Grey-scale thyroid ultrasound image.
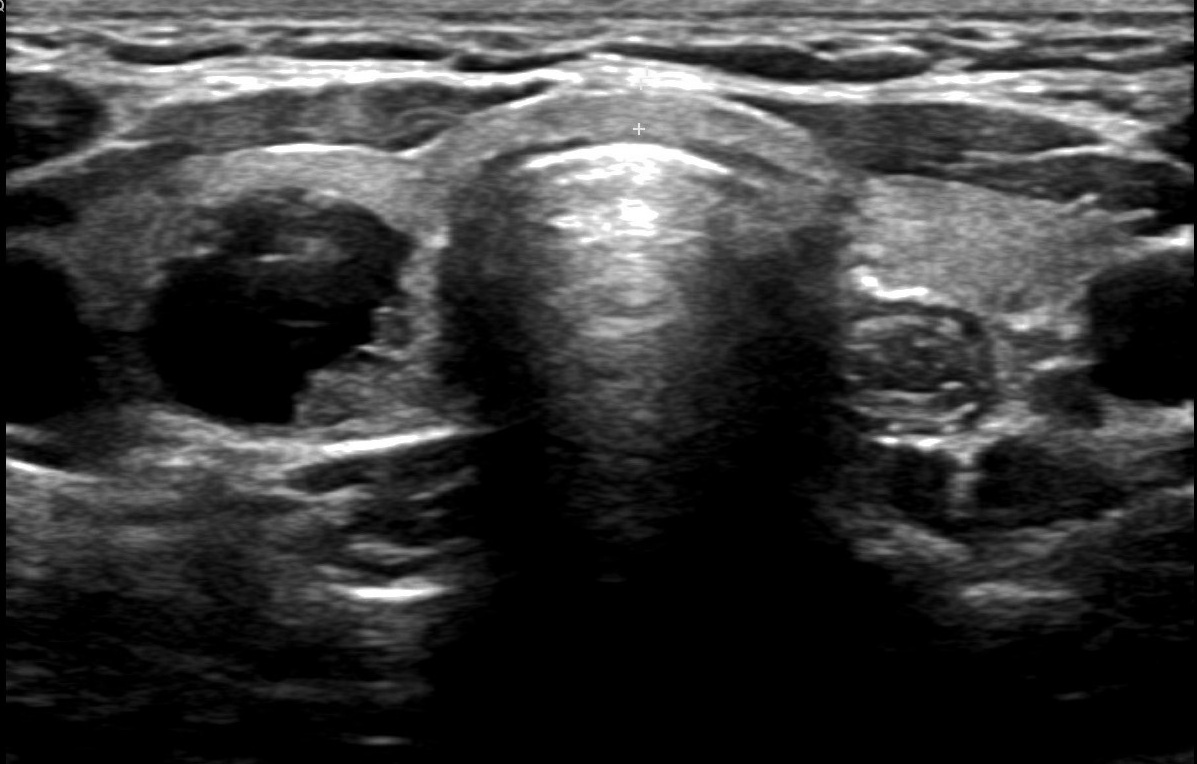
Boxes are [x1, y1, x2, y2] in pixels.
The nodule is at [136, 190, 417, 432]. It was benign on biopsy.